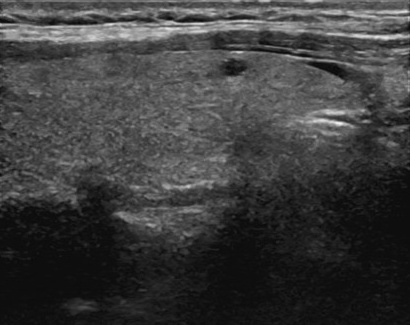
B-mode thyroid ultrasound.
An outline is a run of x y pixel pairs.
Malignant nodule: 215 58 216 67 221 74 240 78 248 71 251 62 246 58 239 58 234 55 227 56 222 59.